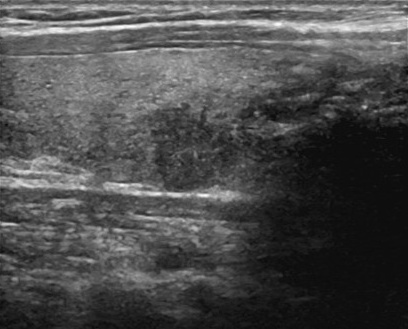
B-mode thyroid ultrasound.
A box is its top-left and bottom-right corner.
Location: (156, 117), (222, 190)
Cytology: malignant